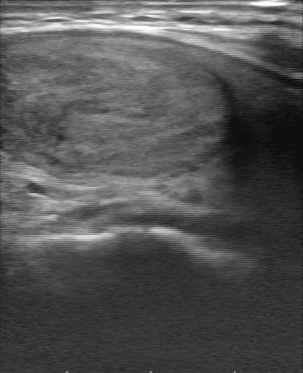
Thyroid sonogram, B-mode.
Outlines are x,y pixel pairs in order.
A nodule is marked at [0,43,1,160,68,184,138,186,209,170,230,155,226,85,211,65,182,46,98,33,43,34]. Biopsy result: malignant.